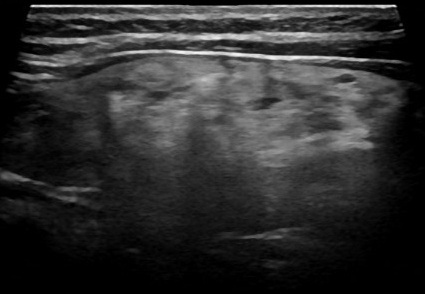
B-mode thyroid ultrasound.
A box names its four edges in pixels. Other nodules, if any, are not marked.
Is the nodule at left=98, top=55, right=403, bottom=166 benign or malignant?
Benign.